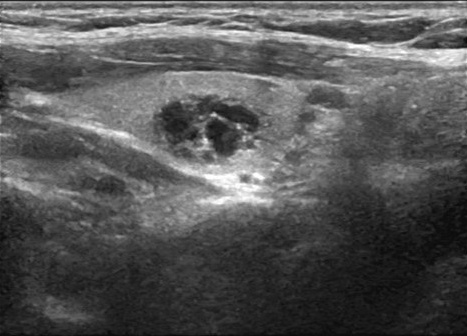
Still image from a thyroid ultrasound examination.
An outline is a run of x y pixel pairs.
There is a thyroid nodule at 148 122 152 145 181 162 216 169 257 155 270 131 273 115 263 107 239 97 186 89 162 98. Needle biopsy: benign.